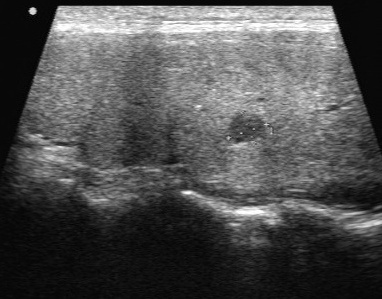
B-mode thyroid ultrasound.
The image carries calipers.
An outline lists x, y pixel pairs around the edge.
There is a thyroid nodule at [224, 120, 222, 132, 230, 144, 253, 146, 261, 142, 268, 134, 268, 119, 254, 112, 237, 112]. Biopsy result: benign.